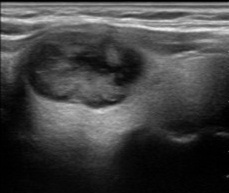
Thyroid sonogram, B-mode.
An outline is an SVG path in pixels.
Ultrasound: The nodule is at M29 45L26 80L32 93L49 102L92 109L127 103L147 74L145 53L134 45L110 35L51 31L41 34Z. Its width is about half of the image's.
Biopsy: benign.